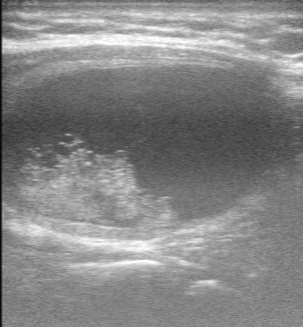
B-mode ultrasound of the thyroid.
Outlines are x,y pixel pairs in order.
A thyroid nodule, benign on biopsy, at [288,113,272,90,234,72,176,65,44,69,21,78,6,105,6,193,17,207,64,223,164,225,214,215,252,197,281,169].